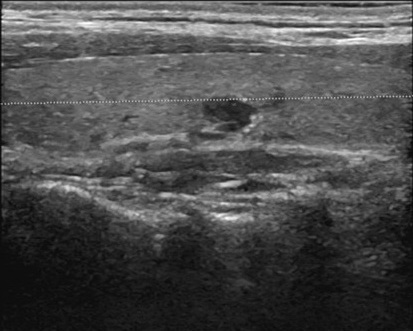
Grey-scale thyroid ultrasound image.
Calipers have been placed.
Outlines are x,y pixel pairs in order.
There is a thyroid nodule at [203,100,203,116,214,122,215,130,230,132,250,132,259,121,256,105,230,92,216,91]. Malignant on needle biopsy.